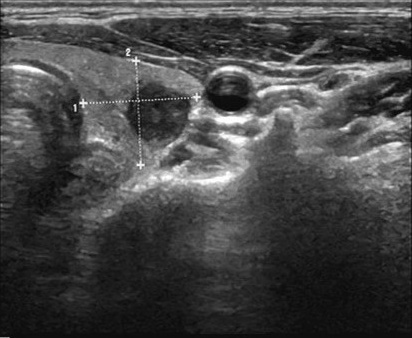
B-mode thyroid ultrasound.
Calipers have been placed.
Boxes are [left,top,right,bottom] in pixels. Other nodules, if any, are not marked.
Findings: Thyroid nodule: [121,73,192,151].
Cytology: benign.